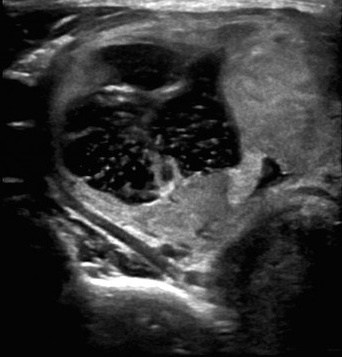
B-mode thyroid ultrasound.
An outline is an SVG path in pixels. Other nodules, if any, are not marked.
Finding: The nodule is at M321 39L284 25L249 24L84 48L60 69L51 89L60 165L88 200L132 234L158 246L209 242L237 207L291 183L322 158L331 140L333 61Z.
Biopsy outcome: benign.